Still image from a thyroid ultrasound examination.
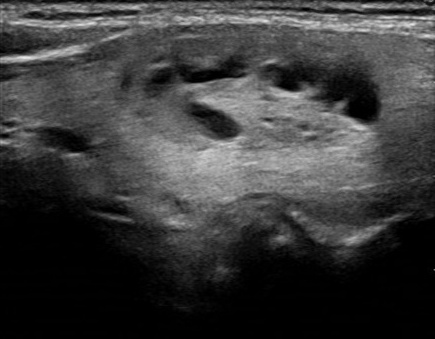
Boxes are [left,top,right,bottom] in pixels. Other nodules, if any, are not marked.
Ultrasound: The nodule is at [120,33,379,147]. It spans about three fifths of the image width.
Biopsy: benign.